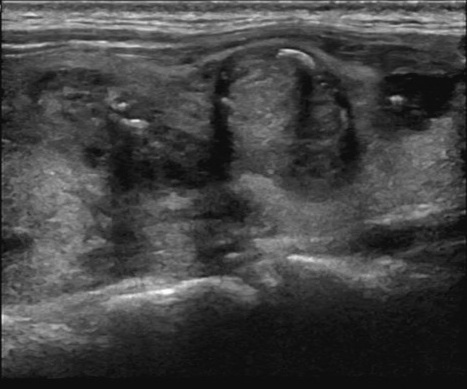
Grey-scale thyroid ultrasound image.
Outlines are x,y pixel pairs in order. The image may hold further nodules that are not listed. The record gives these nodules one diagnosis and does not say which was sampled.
nodule 1: [6,104,8,124,21,137,125,185,194,189,221,173,216,157,148,90,107,70,74,66,39,72,23,79]
nodule 2: [203,65,202,80,215,128,238,171,308,200,330,200,346,194,361,178,369,151,364,117,348,83,320,55,276,42,242,48]
nodule 3: [377,89,377,114,383,127,395,133,415,133,428,129,450,111,455,101,455,88,451,80,444,76,431,73,394,71,383,77]
diagnosis: benign (for the image as a whole)